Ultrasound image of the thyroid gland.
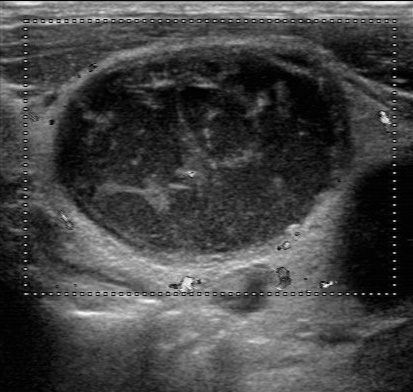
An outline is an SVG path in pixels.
Finding: The nodule is at M332 64L305 50L265 43L163 50L108 64L83 83L57 121L52 173L96 231L144 254L195 259L284 235L337 187L351 159L347 98Z.
Biopsy outcome: benign.